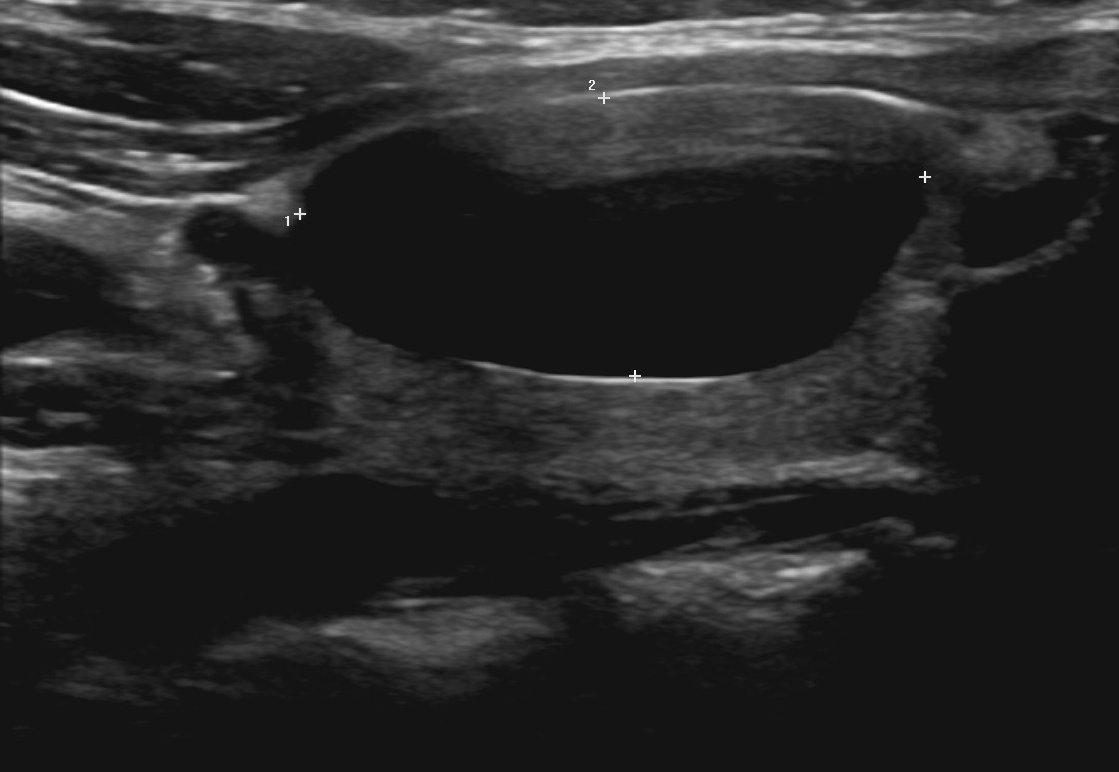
Grey-scale thyroid ultrasound image.
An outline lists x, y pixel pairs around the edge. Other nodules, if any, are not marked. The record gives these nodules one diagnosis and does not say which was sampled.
Findings: There are two marked nodules (left to right): [926, 147, 859, 87, 612, 77, 370, 135, 290, 199, 276, 243, 288, 286, 345, 339, 615, 382, 712, 373, 842, 341, 907, 277]; [1104, 120, 1058, 108, 957, 130, 948, 153, 946, 192, 954, 251, 965, 264, 981, 269, 1013, 266, 1069, 243, 1101, 195, 1111, 140].
Recorded diagnosis: benign, recorded for the image as a whole.